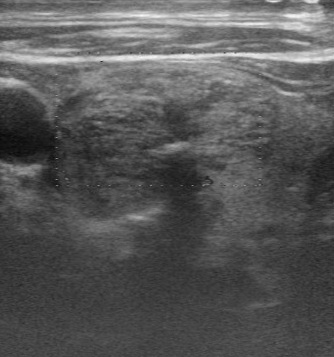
Ultrasound image of the thyroid gland.
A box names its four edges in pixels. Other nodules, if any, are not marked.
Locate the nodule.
left=57, top=68, right=277, bottom=218
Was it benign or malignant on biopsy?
Benign.